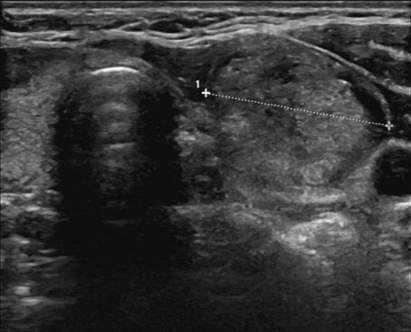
Still image from a thyroid ultrasound examination.
Calipers are visible.
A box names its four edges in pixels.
Finding: Thyroid nodule: left=192, top=34, right=394, bottom=193.
Biopsy outcome: benign.